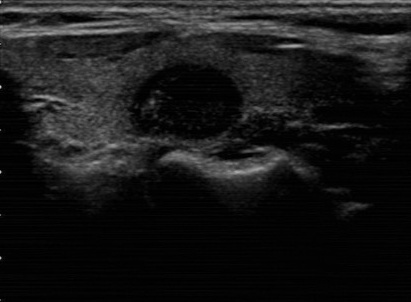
Neck ultrasound showing the thyroid, grey scale.
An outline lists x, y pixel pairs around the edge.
nodule: [132, 86, 125, 105, 124, 124, 129, 132, 141, 137, 199, 141, 214, 139, 235, 122, 242, 107, 242, 96, 235, 78, 221, 67, 197, 60, 164, 60, 143, 73]
biopsy: benign